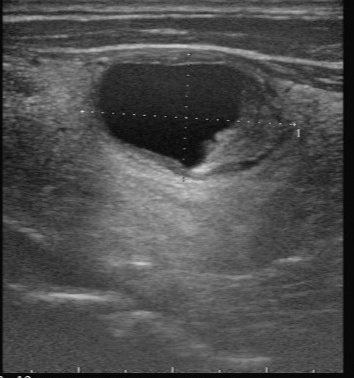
Grey-scale thyroid ultrasound image.
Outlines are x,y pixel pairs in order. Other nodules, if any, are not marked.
nodule: [91,94,91,119,108,145,143,166,175,176,201,176,247,166,278,148,291,128,287,112,270,86,222,63,117,64,103,72]
biopsy: benign